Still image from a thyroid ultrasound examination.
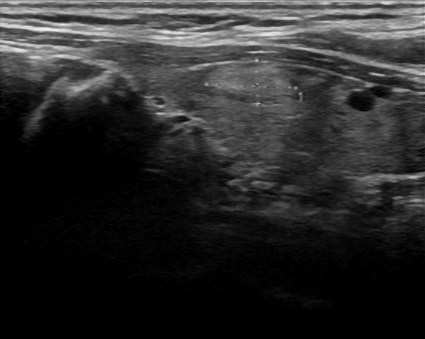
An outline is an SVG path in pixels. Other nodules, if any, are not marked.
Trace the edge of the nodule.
M204 78L205 85L257 106L300 105L303 101L297 91L294 77L267 57L248 55L237 57L208 69Z
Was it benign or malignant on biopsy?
Benign.